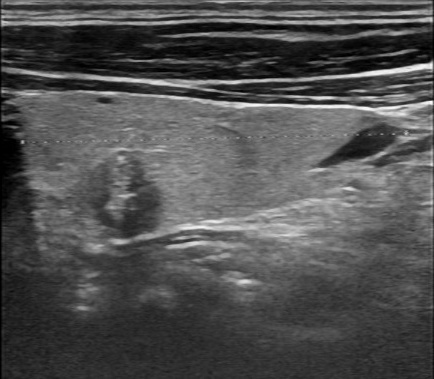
Grey-scale thyroid ultrasound image.
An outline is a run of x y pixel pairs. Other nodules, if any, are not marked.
Malignant nodule (needle biopsy): 113 153 92 165 86 181 86 198 95 218 111 235 123 238 137 237 151 231 159 223 162 210 161 194 150 167 142 159 132 154.